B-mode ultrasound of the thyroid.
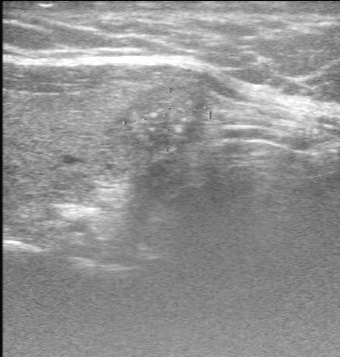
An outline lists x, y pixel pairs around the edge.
A thyroid nodule, malignant on biopsy, at [210, 90, 192, 81, 186, 86, 169, 85, 144, 90, 121, 108, 116, 122, 122, 134, 132, 145, 156, 152, 177, 150, 186, 145, 198, 143, 212, 102]. Its width is about a quarter of the image's.